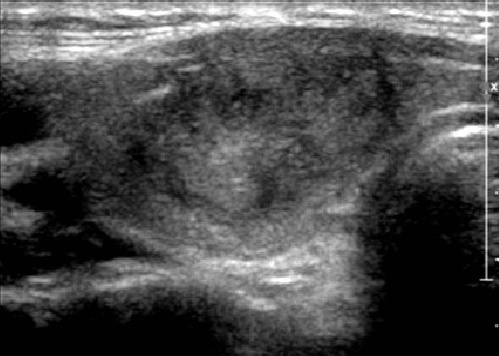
Grey-scale thyroid ultrasound image.
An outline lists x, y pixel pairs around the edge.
Findings: There is a thyroid nodule at [424, 71, 389, 43, 263, 42, 159, 54, 96, 100, 57, 182, 79, 211, 176, 262, 272, 261, 321, 239, 368, 193, 420, 117].
Cytology: malignant.